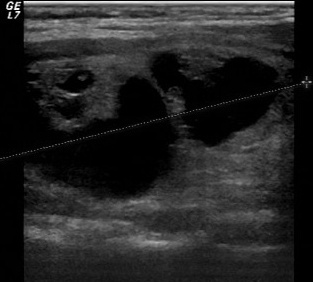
Still image from a thyroid ultrasound examination.
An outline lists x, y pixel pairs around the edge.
A nodule is marked at [281, 65, 261, 49, 226, 42, 104, 43, 45, 51, 24, 84, 26, 161, 51, 188, 102, 198, 156, 190, 196, 171, 258, 125, 284, 92]. Cytology from needle biopsy was benign.